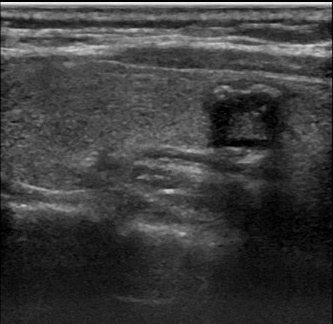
Thyroid ultrasound.
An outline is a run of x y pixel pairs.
Biopsy-proven malignant nodule at 299 91 286 83 258 77 211 77 203 90 200 110 200 128 207 147 268 150 278 145 289 122 290 107.